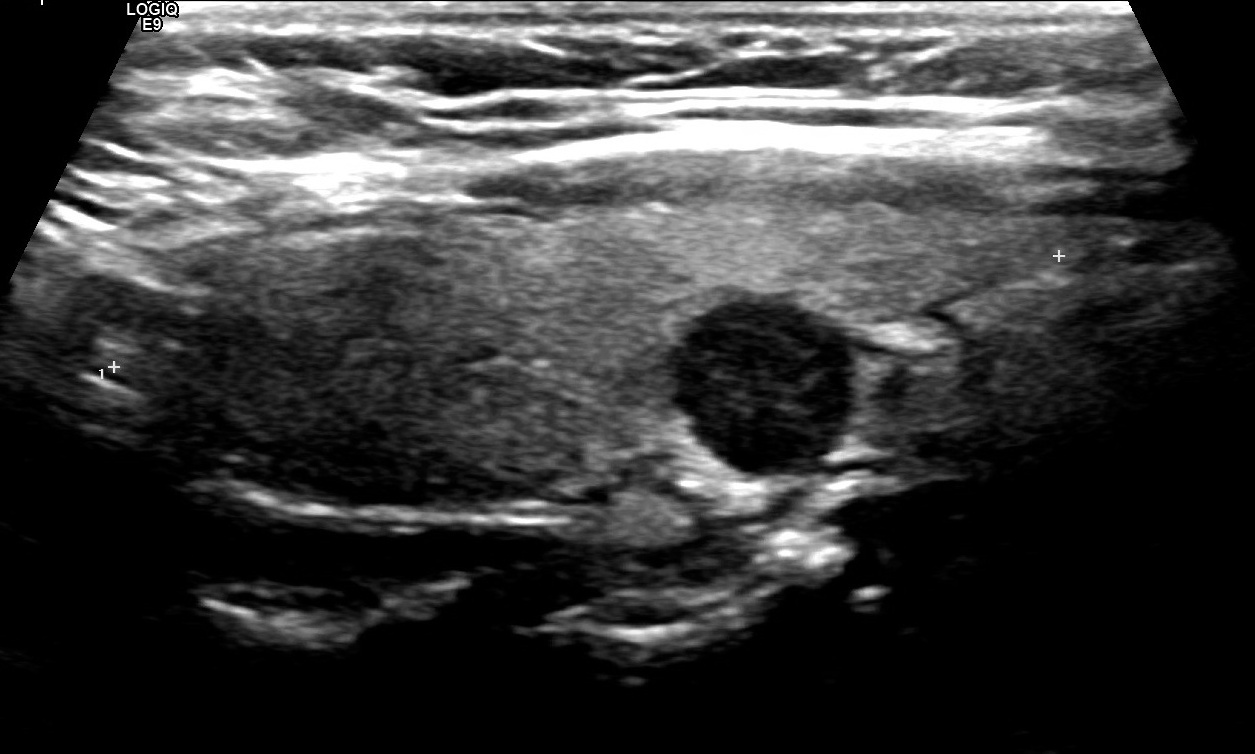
Thyroid sonogram, B-mode.
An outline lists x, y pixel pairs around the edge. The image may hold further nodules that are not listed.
{"nodules": [{"outline": [718, 286, 700, 311, 677, 325, 665, 353, 674, 411, 698, 445, 748, 475, 789, 480, 820, 465, 839, 446, 856, 410, 851, 333, 831, 313, 806, 302, 798, 286]}], "biopsy": "malignant"}